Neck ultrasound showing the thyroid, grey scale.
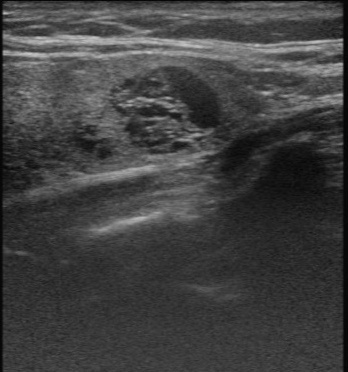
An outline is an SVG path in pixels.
Findings: There is a thyroid nodule at M216 100L188 71L178 66H162L99 96L78 114L71 129V141L78 150L103 155L164 153L211 136L219 123Z.
Cytology: benign.